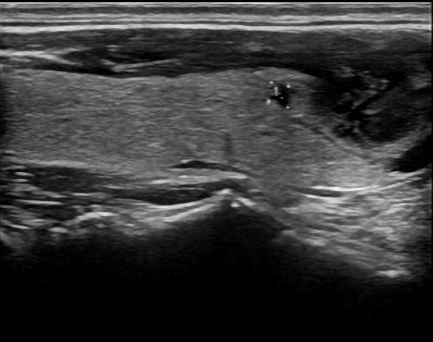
Neck ultrasound showing the thyroid, grey scale.
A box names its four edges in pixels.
Benign nodule: left=266, top=84, right=294, bottom=107.